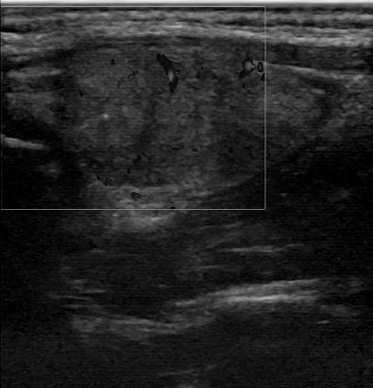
Thyroid ultrasound.
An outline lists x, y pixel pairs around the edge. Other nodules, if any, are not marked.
{"nodules": [{"outline": [349, 96, 337, 78, 250, 57, 219, 37, 74, 41, 42, 52, 47, 74, 8, 77, 6, 87, 50, 96, 51, 125, 83, 186, 159, 188, 190, 200, 237, 189, 316, 142]}], "biopsy": "malignant"}